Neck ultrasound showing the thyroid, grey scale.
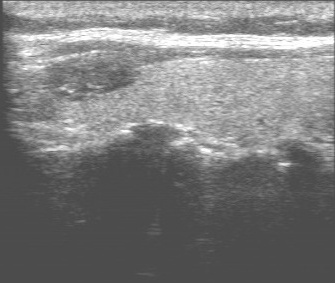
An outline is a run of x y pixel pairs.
Benign nodule (needle biopsy): 129 61 116 52 102 50 52 58 44 68 47 83 56 95 70 99 88 98 100 93 114 91 127 86 133 77.